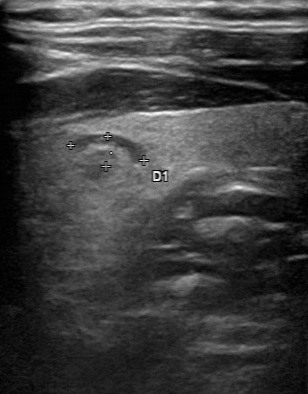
Neck ultrasound showing the thyroid, grey scale.
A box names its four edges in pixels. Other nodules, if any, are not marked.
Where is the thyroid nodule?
left=65, top=131, right=149, bottom=189
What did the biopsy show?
Biopsy result: benign.